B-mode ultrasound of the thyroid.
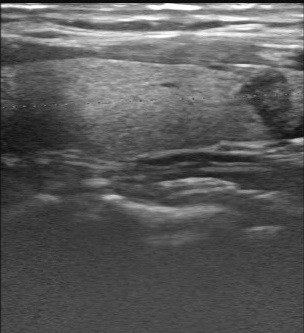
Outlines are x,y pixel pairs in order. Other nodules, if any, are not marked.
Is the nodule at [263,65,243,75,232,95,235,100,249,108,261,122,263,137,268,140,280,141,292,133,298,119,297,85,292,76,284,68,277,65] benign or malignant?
It was malignant on biopsy.